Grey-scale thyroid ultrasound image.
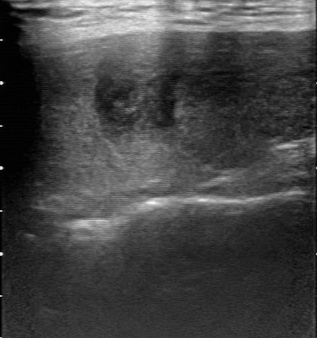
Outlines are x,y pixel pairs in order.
Nodule: [89,105,96,118,159,143,170,155,194,167,223,172,246,169,266,146,317,136,317,70,264,72,181,62,153,72,144,82,99,74]
Biopsy result: malignant